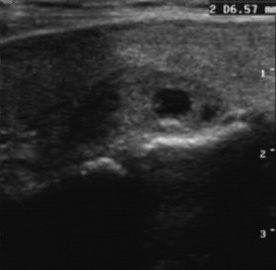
Still image from a thyroid ultrasound examination.
Calipers are visible.
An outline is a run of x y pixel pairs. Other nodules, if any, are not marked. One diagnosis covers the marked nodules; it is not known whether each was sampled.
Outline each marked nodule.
Two nodules are marked, from left to right: 124 87 115 82 92 80 75 89 38 120 35 132 38 152 47 158 61 159 88 153 105 144 120 130 127 99; 148 96 148 108 158 123 167 130 183 136 195 136 205 129 211 129 219 125 223 114 231 107 231 96 208 79 190 75 164 76.
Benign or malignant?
The diagnosis recorded for this image is malignant.